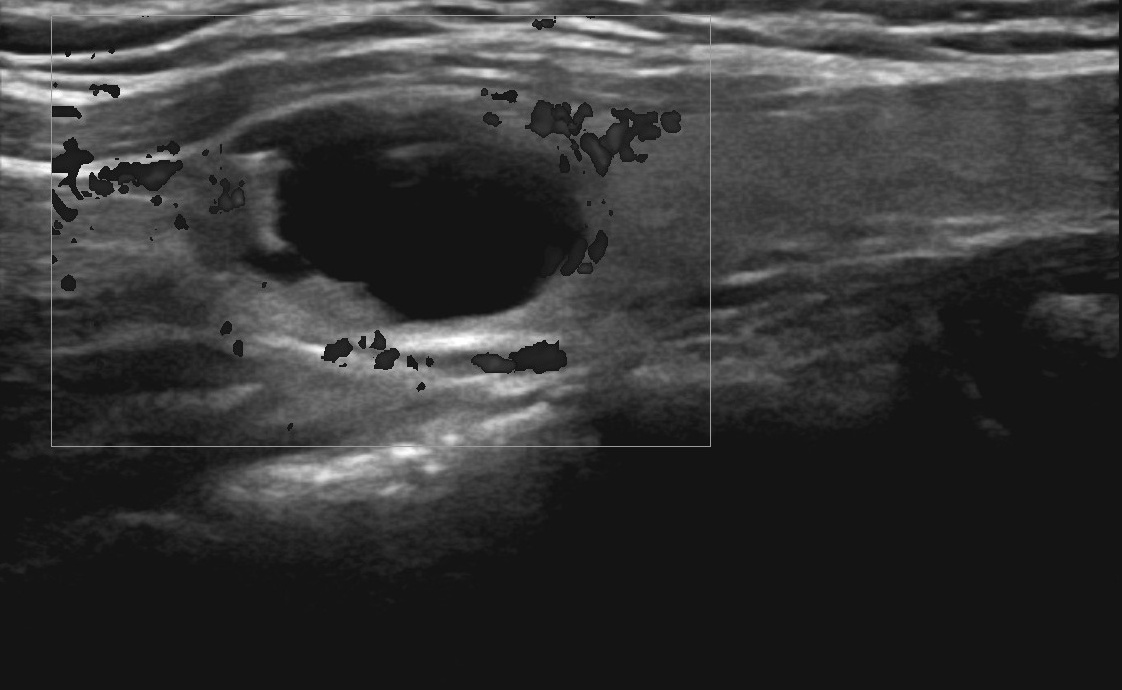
Thyroid ultrasound.
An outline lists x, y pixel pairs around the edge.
nodule: [208, 154, 202, 206, 215, 255, 245, 281, 340, 321, 447, 327, 526, 310, 577, 278, 605, 214, 595, 171, 549, 125, 441, 87, 324, 94, 221, 134]
biopsy: benign